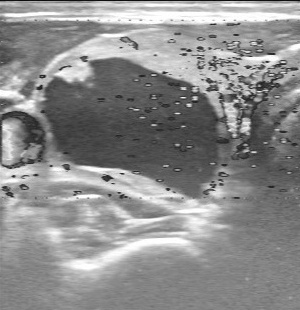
Ultrasound image of the thyroid gland.
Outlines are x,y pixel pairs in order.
Biopsy-proven benign nodule at [42,79,35,111,45,134,48,159,123,177,186,200,205,198,219,186,226,165,226,122,212,95,192,80,131,54,65,59].